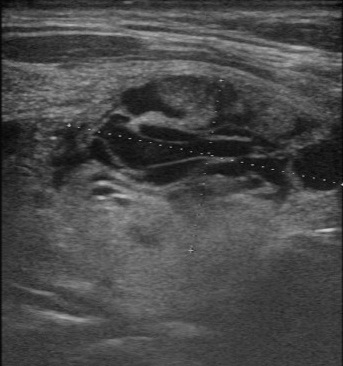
Thyroid sonogram, B-mode.
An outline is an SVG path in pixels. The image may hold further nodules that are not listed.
Finding: A nodule is marked at M45 156L46 173L57 185L90 162L141 183L272 196L326 193L340 184L343 153L327 126L258 93L199 78L159 80L115 97L65 130Z.
Biopsy outcome: benign.